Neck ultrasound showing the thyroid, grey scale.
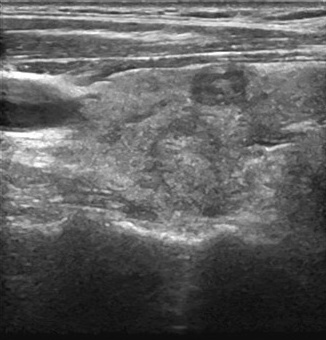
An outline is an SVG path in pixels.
Thyroid nodule: M256 66L231 58L197 70L184 104L155 131L135 185L153 191L176 218L230 220L246 214L256 183L252 162L307 142L311 132L288 128L291 116Z. Malignant on needle biopsy.